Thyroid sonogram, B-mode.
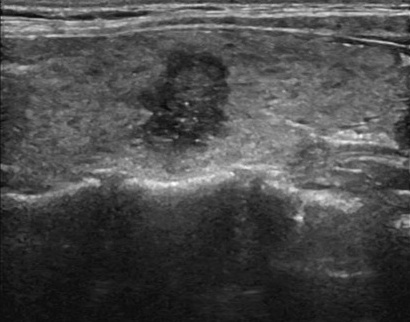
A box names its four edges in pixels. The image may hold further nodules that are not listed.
There is a thyroid nodule at left=127, top=40, right=234, bottom=157. Cytology from needle biopsy was malignant.